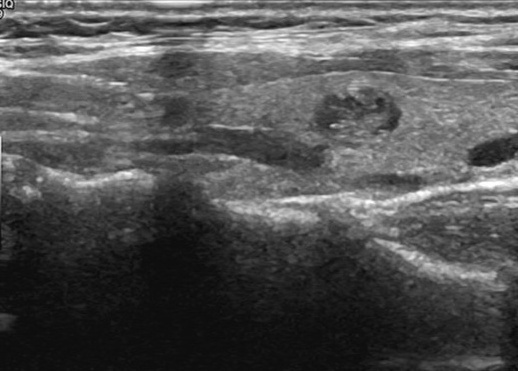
Thyroid sonogram, B-mode.
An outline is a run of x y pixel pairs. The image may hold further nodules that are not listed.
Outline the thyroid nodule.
310 125 319 135 353 146 377 142 398 131 403 119 398 104 389 93 372 90 347 90 321 101 312 109
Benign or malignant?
Malignant.